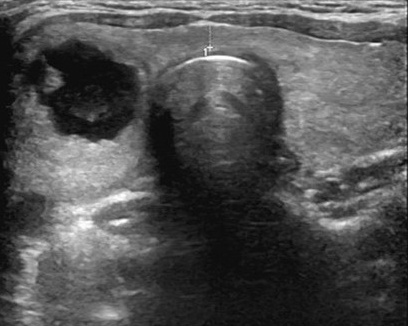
Thyroid sonogram, B-mode.
The image carries calipers.
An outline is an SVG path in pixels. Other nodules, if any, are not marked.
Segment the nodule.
M43 42L27 58L23 70L28 110L49 128L89 144H109L124 135L136 117L140 102L136 71L107 47L87 38H52Z
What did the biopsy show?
Benign.